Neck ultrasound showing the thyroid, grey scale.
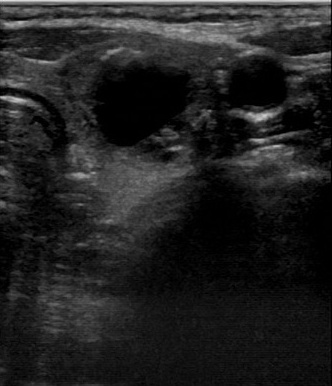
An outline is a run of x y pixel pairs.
Finding: Thyroid nodule: 96 72 96 114 106 140 114 147 132 146 187 110 193 104 197 92 191 74 181 67 161 62 106 62.
Biopsy outcome: benign.